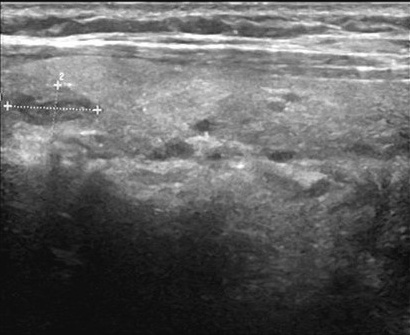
Still image from a thyroid ultrasound examination.
Calipers have been placed.
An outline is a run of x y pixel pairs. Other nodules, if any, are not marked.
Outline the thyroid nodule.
10 103 16 118 42 126 86 127 101 118 101 108 95 100 60 83 42 83 29 86 17 92
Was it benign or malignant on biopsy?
Needle biopsy: benign.